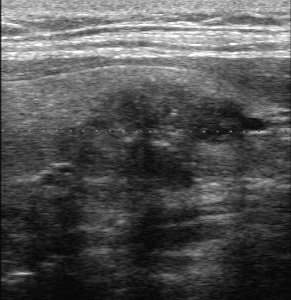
Neck ultrasound showing the thyroid, grey scale.
The image carries calipers.
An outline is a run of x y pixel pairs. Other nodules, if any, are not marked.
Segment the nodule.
268 116 218 91 131 81 106 91 45 137 23 181 20 257 38 299 180 300 206 235 203 150 223 145 249 152 273 142
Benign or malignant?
Needle biopsy: malignant.